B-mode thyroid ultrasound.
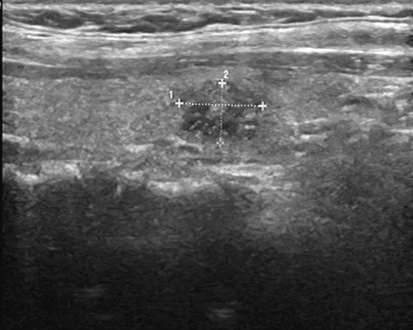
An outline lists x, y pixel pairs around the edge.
Thyroid nodule: [180, 88, 175, 102, 177, 119, 184, 133, 201, 140, 222, 145, 239, 143, 262, 119, 261, 93, 249, 81, 228, 78, 204, 78, 191, 81]. Its width is about a fifth of the image's. Benign on needle biopsy.